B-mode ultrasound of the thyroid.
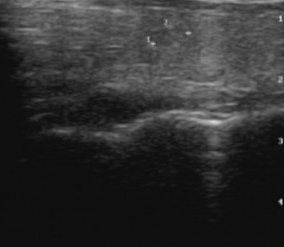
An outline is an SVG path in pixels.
Biopsy-proven benign nodule at M147 27V35L150 42L159 46L178 47L192 40L194 36L193 26L177 20L153 19Z.